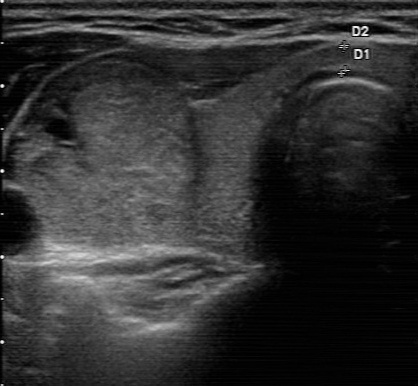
Grey-scale thyroid ultrasound image.
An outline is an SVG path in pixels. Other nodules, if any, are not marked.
Biopsy-proven benign nodule at M115 57L75 67L56 79L18 124L11 158L21 186L38 200L64 241L88 250L134 251L166 239L189 206L191 133L188 113L171 84L141 60Z. Its width is about two fifths of the image's.